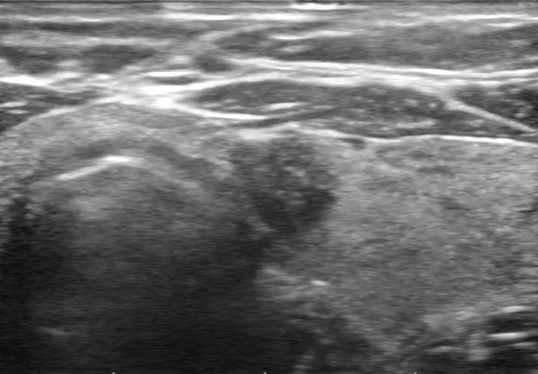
Grey-scale thyroid ultrasound image.
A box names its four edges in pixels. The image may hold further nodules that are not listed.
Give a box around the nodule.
left=223, top=134, right=349, bottom=237
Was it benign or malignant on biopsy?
Malignant on needle biopsy.